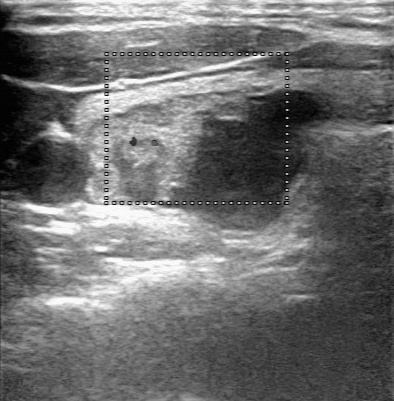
Ultrasound image of the thyroid gland.
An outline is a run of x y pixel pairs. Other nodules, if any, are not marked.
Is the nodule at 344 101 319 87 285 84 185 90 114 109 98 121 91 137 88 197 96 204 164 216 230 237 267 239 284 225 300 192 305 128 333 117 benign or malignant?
Benign.